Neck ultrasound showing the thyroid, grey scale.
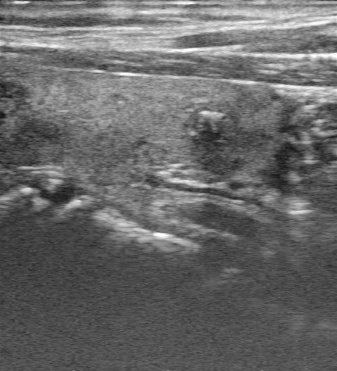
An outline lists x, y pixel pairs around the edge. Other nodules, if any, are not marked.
{"nodules": [{"outline": [177, 138, 190, 162, 213, 175, 290, 197, 319, 196, 337, 187, 335, 102, 289, 94, 263, 82, 219, 81, 205, 103, 185, 114]}], "biopsy": "benign"}